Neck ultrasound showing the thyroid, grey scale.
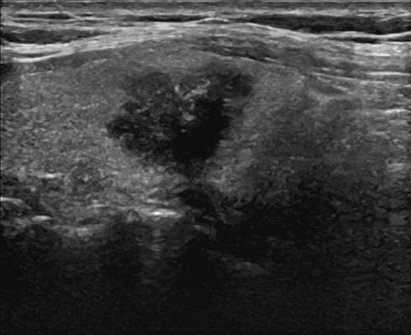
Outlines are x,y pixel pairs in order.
A focal thyroid nodule is seen at [257,77,240,63,215,55,187,66,167,67,148,60,127,65,113,78,116,100,101,122,103,132,133,167,195,186,224,182,224,168,250,127,247,111]. Its width is about two fifths of the image's. Needle biopsy: malignant.